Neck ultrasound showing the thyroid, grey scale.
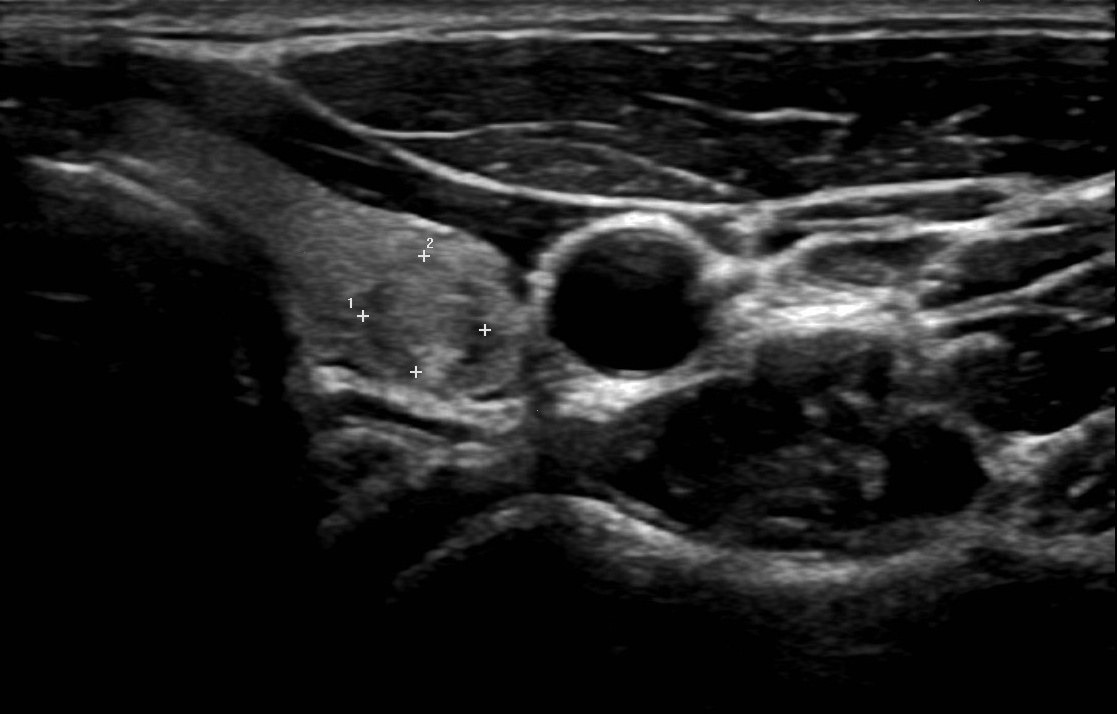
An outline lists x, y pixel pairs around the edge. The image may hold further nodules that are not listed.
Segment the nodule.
[408, 253, 351, 294, 351, 311, 380, 368, 448, 405, 460, 379, 485, 356, 494, 315, 491, 288, 474, 272, 446, 256]
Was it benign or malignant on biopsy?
Benign.